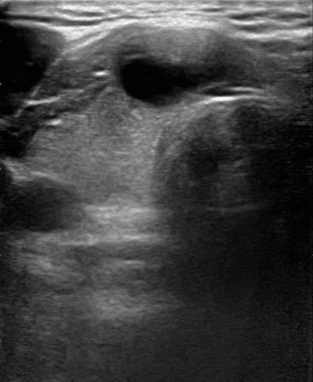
Thyroid sonogram, B-mode.
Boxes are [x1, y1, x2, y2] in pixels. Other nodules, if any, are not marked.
Ultrasound: The nodule is at [112, 25, 270, 109]. It spans about half of the image width.
Biopsy: benign.